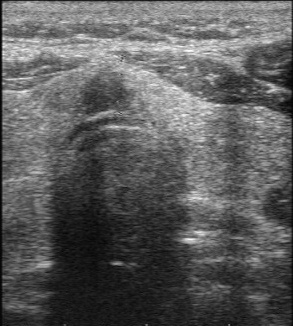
Grey-scale thyroid ultrasound image.
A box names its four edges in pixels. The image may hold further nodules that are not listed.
nodule: left=79, top=64, right=138, bottom=117
biopsy: malignant